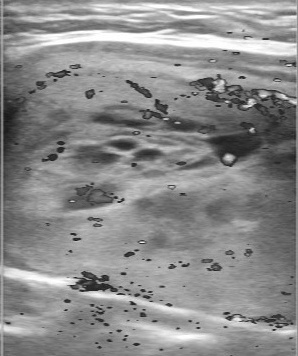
Thyroid ultrasound.
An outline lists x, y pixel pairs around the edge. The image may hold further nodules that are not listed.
{"nodules": [{"outline": [10, 195, 25, 204, 91, 202, 247, 158, 260, 138, 230, 125, 172, 112, 119, 106, 69, 111, 52, 119, 10, 168]}], "biopsy": "benign"}